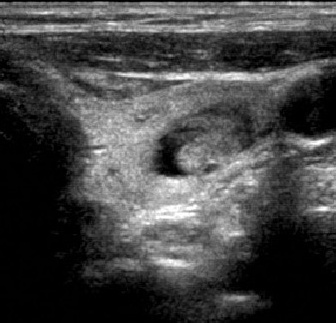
Still image from a thyroid ultrasound examination.
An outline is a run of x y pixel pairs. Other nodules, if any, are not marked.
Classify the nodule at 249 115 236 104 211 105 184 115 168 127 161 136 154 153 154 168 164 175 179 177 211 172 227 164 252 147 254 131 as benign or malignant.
Biopsy result: benign.